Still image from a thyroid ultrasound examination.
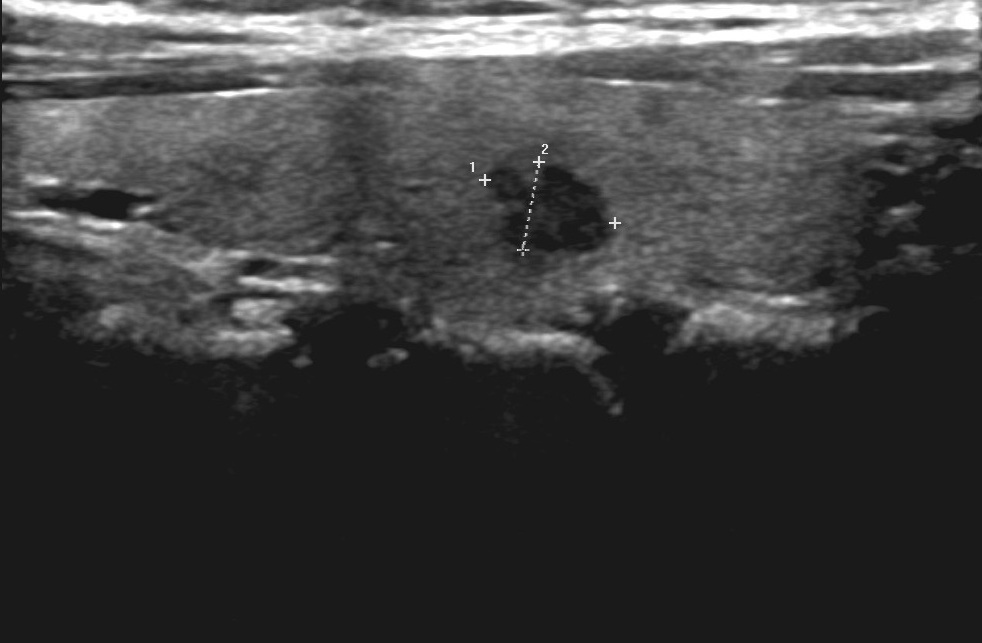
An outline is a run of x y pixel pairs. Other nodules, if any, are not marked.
Malignant nodule (needle biopsy): 491 164 484 180 489 203 502 233 523 255 547 261 576 261 602 247 614 225 605 198 554 157 532 153 514 154.